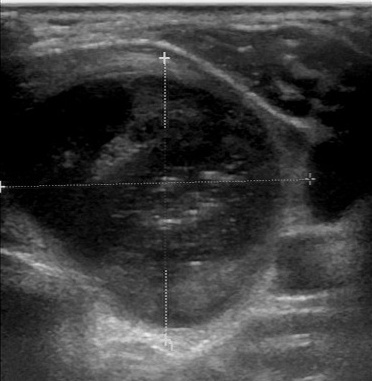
Grey-scale thyroid ultrasound image.
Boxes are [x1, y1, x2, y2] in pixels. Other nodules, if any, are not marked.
Thyroid nodule: [0, 44, 311, 348]. Needle biopsy: benign.